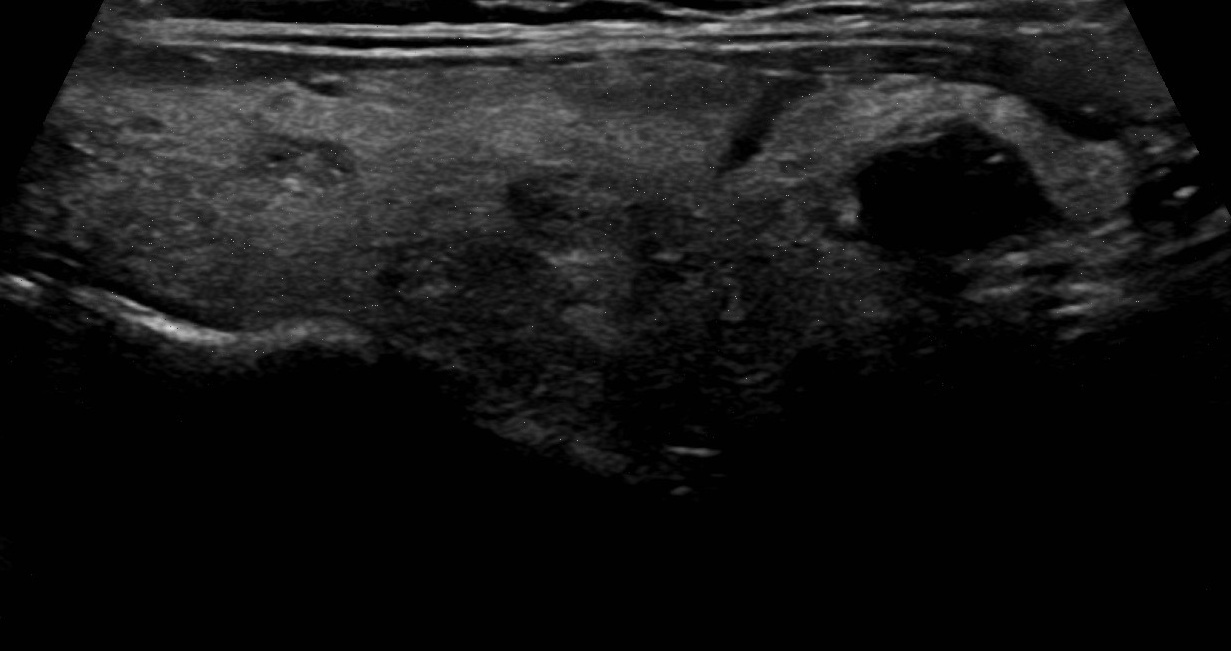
B-mode thyroid ultrasound.
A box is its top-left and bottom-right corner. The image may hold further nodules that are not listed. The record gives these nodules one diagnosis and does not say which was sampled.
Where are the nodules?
There are two marked nodules (left to right): (396, 161), (770, 378); (726, 54), (1176, 274).
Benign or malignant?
One diagnosis is recorded for this image: benign.